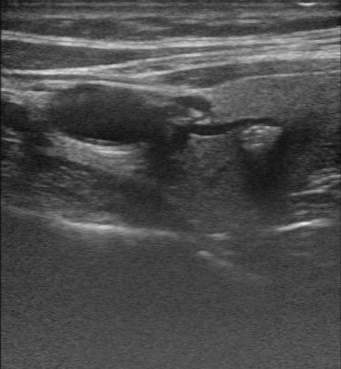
B-mode thyroid ultrasound.
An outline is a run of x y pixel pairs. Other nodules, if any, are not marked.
There is a thyroid nodule at 282 125 260 121 252 123 241 130 237 142 243 156 249 162 263 164 281 143 286 130. It was malignant on biopsy.